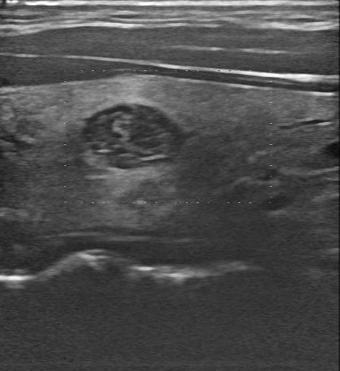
Still image from a thyroid ultrasound examination.
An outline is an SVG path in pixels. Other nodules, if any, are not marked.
Ultrasound: A focal thyroid nodule is seen at M78 116L80 143L97 161L113 170L135 172L165 168L180 160L187 145L188 137L182 124L154 105L142 102H118L96 109L88 115Z.
Biopsy: malignant.